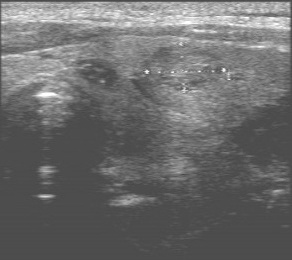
B-mode ultrasound of the thyroid.
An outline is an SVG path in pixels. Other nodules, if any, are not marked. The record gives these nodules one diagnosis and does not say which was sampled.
Two nodules are marked, from left to right: M73 59V73L84 84L111 88L122 79V68L102 57L81 55Z; M137 77L142 94L156 102L180 101L224 89L227 86L230 72L219 57L202 47L157 45L150 47Z. The diagnosis recorded for this image is benign.